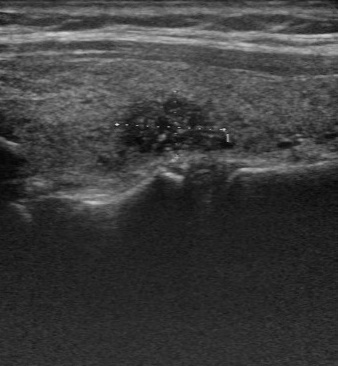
B-mode thyroid ultrasound.
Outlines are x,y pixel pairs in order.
Thyroid nodule: [94,160,110,176,125,173,146,162,172,162,192,152,203,155,238,147,236,140,224,132,203,104,176,89,169,91,155,87,147,88,140,95,130,95,121,105,113,108,107,130,118,148,111,155,99,154]. Its width is about two fifths of the image's. Malignant on needle biopsy.